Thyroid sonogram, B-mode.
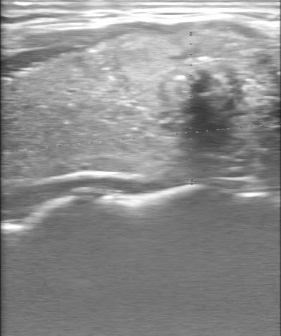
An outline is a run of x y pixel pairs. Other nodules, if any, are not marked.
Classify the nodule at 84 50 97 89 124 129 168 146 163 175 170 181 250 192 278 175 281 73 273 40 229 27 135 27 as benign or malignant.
Malignant on needle biopsy.